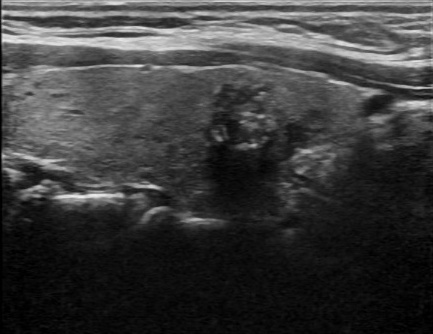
Thyroid sonogram, B-mode.
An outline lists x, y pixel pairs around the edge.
A nodule is marked at [222, 85, 211, 100, 211, 123, 208, 134, 213, 143, 229, 150, 239, 150, 263, 146, 269, 142, 282, 121, 282, 97, 270, 84, 237, 82]. Malignant on needle biopsy.